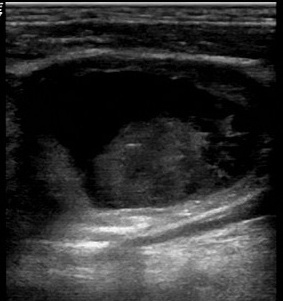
Still image from a thyroid ultrasound examination.
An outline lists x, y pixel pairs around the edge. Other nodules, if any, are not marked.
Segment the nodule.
[12, 70, 8, 198, 26, 237, 66, 244, 153, 243, 239, 222, 267, 191, 278, 105, 274, 79, 262, 62, 180, 46, 80, 44, 28, 57]
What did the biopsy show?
Benign.